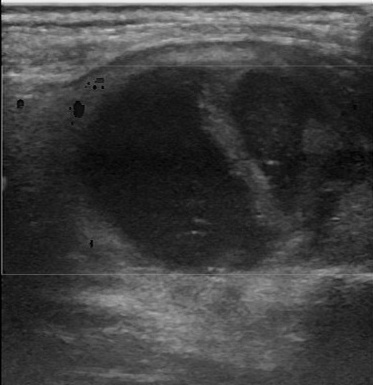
Thyroid ultrasound.
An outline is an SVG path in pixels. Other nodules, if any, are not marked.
Thyroid nodule: M371 62L282 46L155 59L73 111L66 177L86 217L149 268L192 279H278L316 266L344 212L373 182Z. Cytology from needle biopsy was benign.